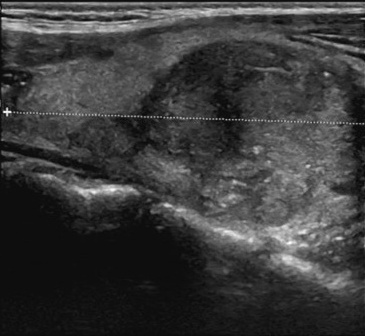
Grey-scale thyroid ultrasound image.
The image carries calipers.
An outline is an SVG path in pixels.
Ultrasound: A focal thyroid nodule is seen at M64 134L65 153L257 248L365 279V72L335 45L317 51L238 38L200 42L144 72L147 90L113 113L82 118Z.
Biopsy: malignant.